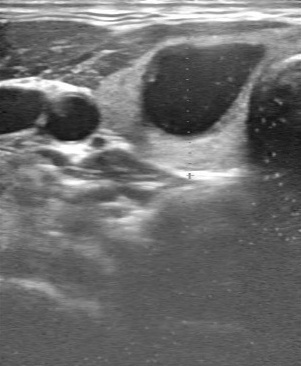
Grey-scale thyroid ultrasound image.
The image carries calipers.
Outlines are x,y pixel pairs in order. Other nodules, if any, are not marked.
Findings: The nodule is at [267,44,231,41,198,46,174,40,148,54,141,71,141,119,148,126,180,137,199,135,215,127,227,116,267,52].
Cytology: benign.